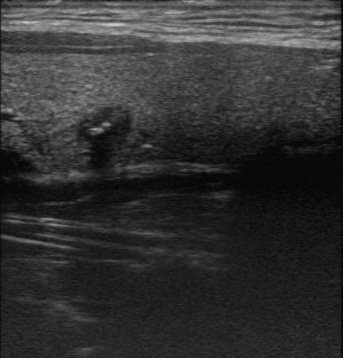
B-mode ultrasound of the thyroid.
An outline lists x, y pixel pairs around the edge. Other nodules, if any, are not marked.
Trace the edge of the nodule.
[95, 108, 85, 115, 78, 128, 78, 144, 84, 161, 92, 171, 105, 173, 129, 171, 142, 151, 143, 133, 142, 125, 138, 117, 129, 109, 123, 107]
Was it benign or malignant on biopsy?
Cytology from needle biopsy was benign.